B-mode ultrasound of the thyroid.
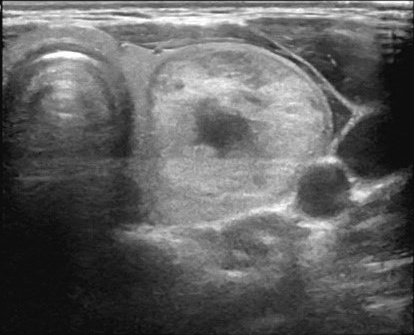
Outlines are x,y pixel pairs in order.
Nodule: [157,61,144,92,144,145,155,161,154,177,165,191,206,206,266,208,296,195,309,165,327,154,335,134,331,100,293,61,266,47,232,41,180,47]
Biopsy result: benign